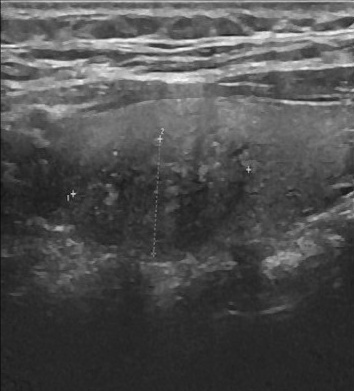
B-mode thyroid ultrasound.
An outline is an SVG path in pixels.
A thyroid nodule, malignant on biopsy, at M245 132L224 126L186 132L129 125L71 160L64 183L67 224L91 245L116 249L149 263L177 264L197 254L232 216L253 182V148Z.